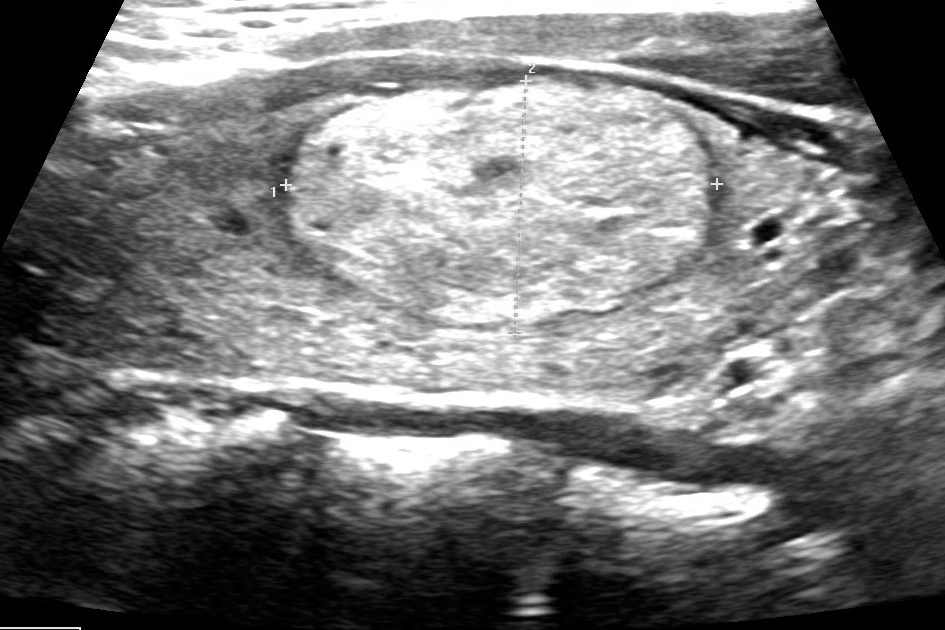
Thyroid sonogram, B-mode.
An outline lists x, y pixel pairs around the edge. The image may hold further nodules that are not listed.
{"nodules": [{"outline": [732, 179, 721, 150, 686, 119, 587, 84, 528, 78, 348, 106, 301, 135, 275, 172, 272, 207, 282, 246, 332, 291, 478, 337, 521, 337, 603, 321, 700, 274, 729, 222]}], "biopsy": "benign"}